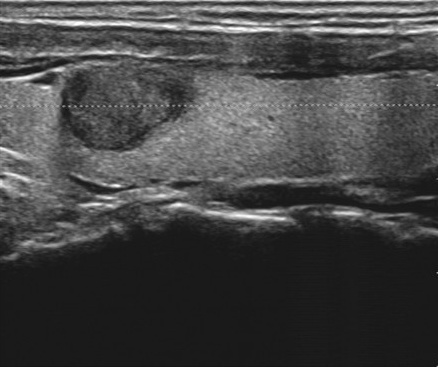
Thyroid sonogram, B-mode.
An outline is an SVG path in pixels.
A focal thyroid nodule is seen at M180 70L153 63L87 67L62 83L55 107L63 124L82 142L104 151L135 149L150 136L156 125L179 121L185 114L191 89Z. It spans about a third of the image width. Biopsy result: malignant.